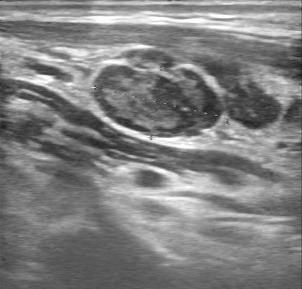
Still image from a thyroid ultrasound examination.
Calipers are visible.
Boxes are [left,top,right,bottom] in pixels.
Biopsy-proven malignant nodule at [91,46,228,139]. Its width is about half of the image's.